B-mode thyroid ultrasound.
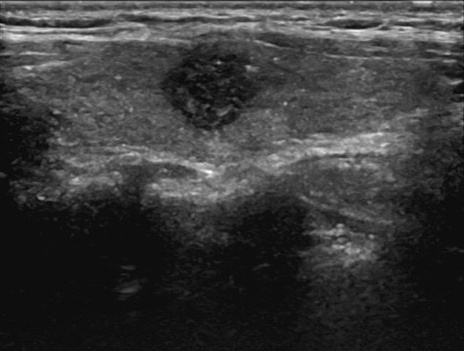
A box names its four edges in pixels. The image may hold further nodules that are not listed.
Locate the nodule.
left=159, top=48, right=257, bottom=132
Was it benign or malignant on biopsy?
Malignant.